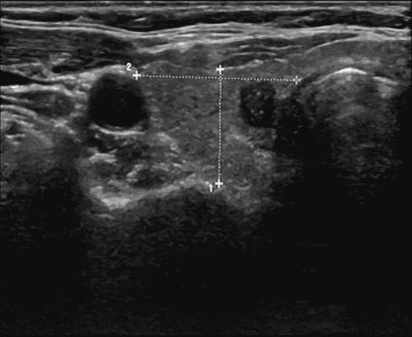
B-mode thyroid ultrasound.
Calipers have been placed.
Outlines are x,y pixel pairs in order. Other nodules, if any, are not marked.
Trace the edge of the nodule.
[240,83,238,89,238,117,243,127,249,129,273,129,278,115,278,94,275,84,269,78,261,75]
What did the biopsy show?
Needle biopsy: malignant.